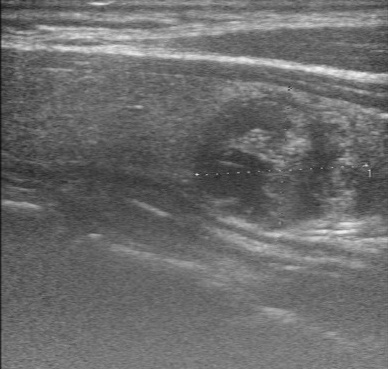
Neck ultrasound showing the thyroid, grey scale.
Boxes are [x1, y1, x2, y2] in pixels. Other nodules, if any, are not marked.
{"nodules": [{"box": [196, 93, 371, 227]}], "biopsy": "benign"}